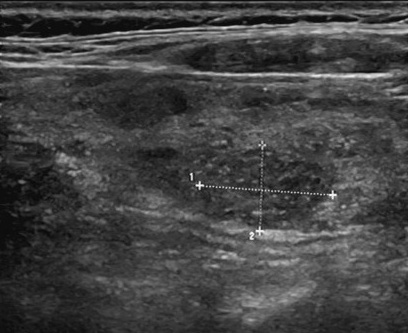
Neck ultrasound showing the thyroid, grey scale.
Calipers have been placed.
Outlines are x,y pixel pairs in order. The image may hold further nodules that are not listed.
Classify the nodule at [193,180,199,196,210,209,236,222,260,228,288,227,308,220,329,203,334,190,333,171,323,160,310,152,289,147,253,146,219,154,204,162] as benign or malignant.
Benign on needle biopsy.